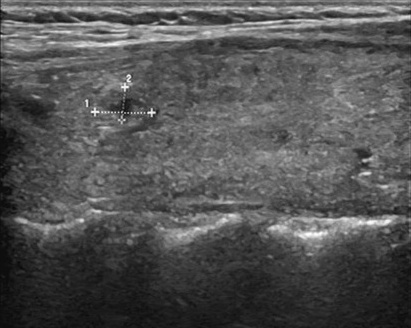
Grey-scale thyroid ultrasound image.
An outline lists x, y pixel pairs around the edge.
A nodule is marked at [146, 93, 141, 89, 131, 85, 117, 87, 107, 91, 100, 99, 94, 112, 97, 123, 105, 129, 112, 130, 134, 130, 149, 123, 152, 114, 152, 103]. Benign on needle biopsy.